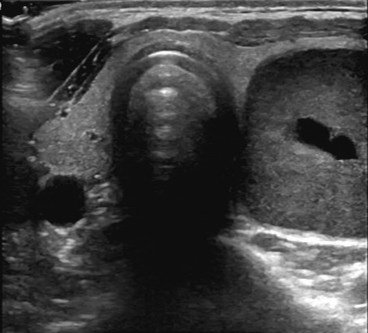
Still image from a thyroid ultrasound examination.
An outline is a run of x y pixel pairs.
Findings: There is a thyroid nodule at 266 57 251 69 247 81 240 173 245 217 252 224 283 233 367 238 367 48 291 48. It spans about a third of the image width.
Cytology: malignant.